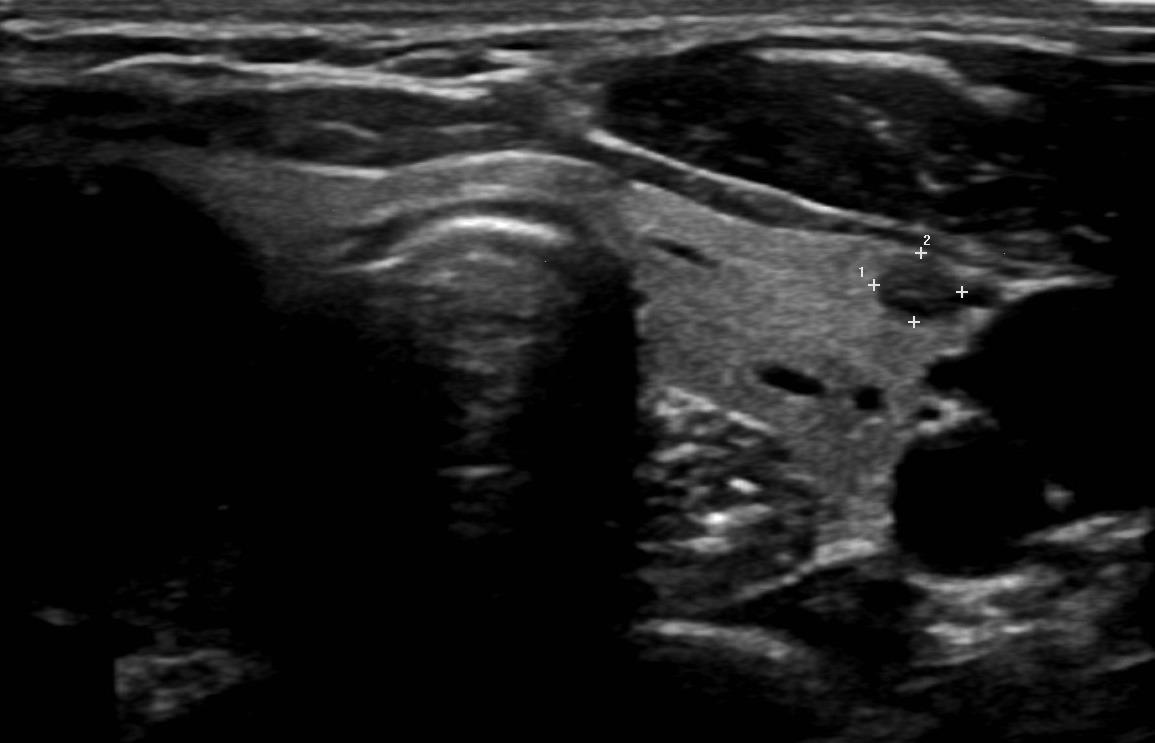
Still image from a thyroid ultrasound examination.
Calipers have been placed.
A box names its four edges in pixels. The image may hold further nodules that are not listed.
nodule: left=871, top=251, right=1008, bottom=331
diagnosis: benign